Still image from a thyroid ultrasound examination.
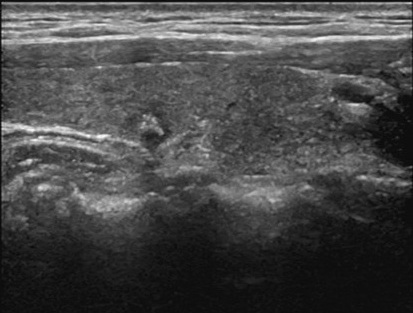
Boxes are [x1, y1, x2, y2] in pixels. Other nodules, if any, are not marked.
{"nodules": [{"box": [127, 110, 167, 148]}], "recorded_diagnosis": "malignant"}